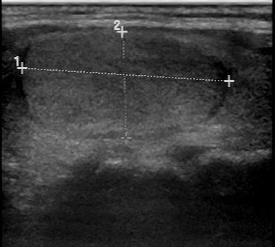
Grey-scale thyroid ultrasound image.
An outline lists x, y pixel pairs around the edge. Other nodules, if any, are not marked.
{"nodules": [{"outline": [21, 62, 23, 112, 40, 130, 67, 140, 147, 142, 181, 136, 209, 122, 224, 94, 219, 60, 172, 28, 43, 28, 32, 39]}], "biopsy": "benign"}